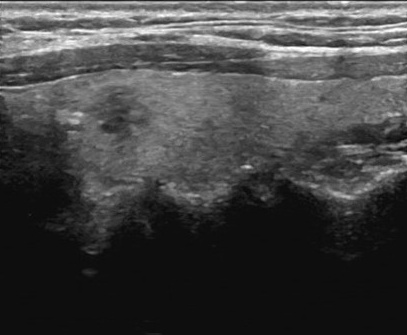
Thyroid sonogram, B-mode.
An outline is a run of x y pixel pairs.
The nodule is at 107 84 101 86 90 95 84 109 92 115 100 133 108 140 109 145 121 150 128 140 135 137 151 125 151 113 137 87 123 84. Benign on needle biopsy.